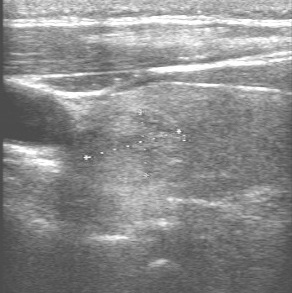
B-mode ultrasound of the thyroid.
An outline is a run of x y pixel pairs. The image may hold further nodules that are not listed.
Ultrasound: There is a thyroid nodule at 80 130 79 157 84 171 95 178 137 184 170 176 181 167 185 152 185 133 174 116 157 107 119 107 90 118.
Biopsy: benign.